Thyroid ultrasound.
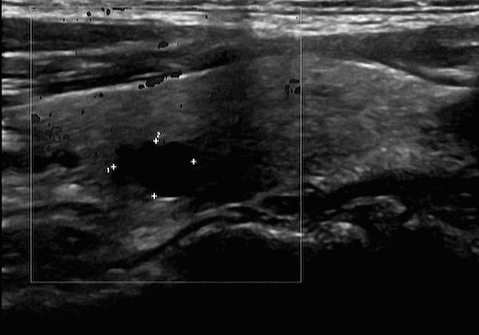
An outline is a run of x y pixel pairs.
Finding: A nodule is marked at 110 154 109 168 111 174 125 191 140 199 190 195 197 191 201 183 202 170 199 158 194 149 185 143 153 139 131 140 116 146. It spans about a fifth of the image width.
Biopsy outcome: benign.